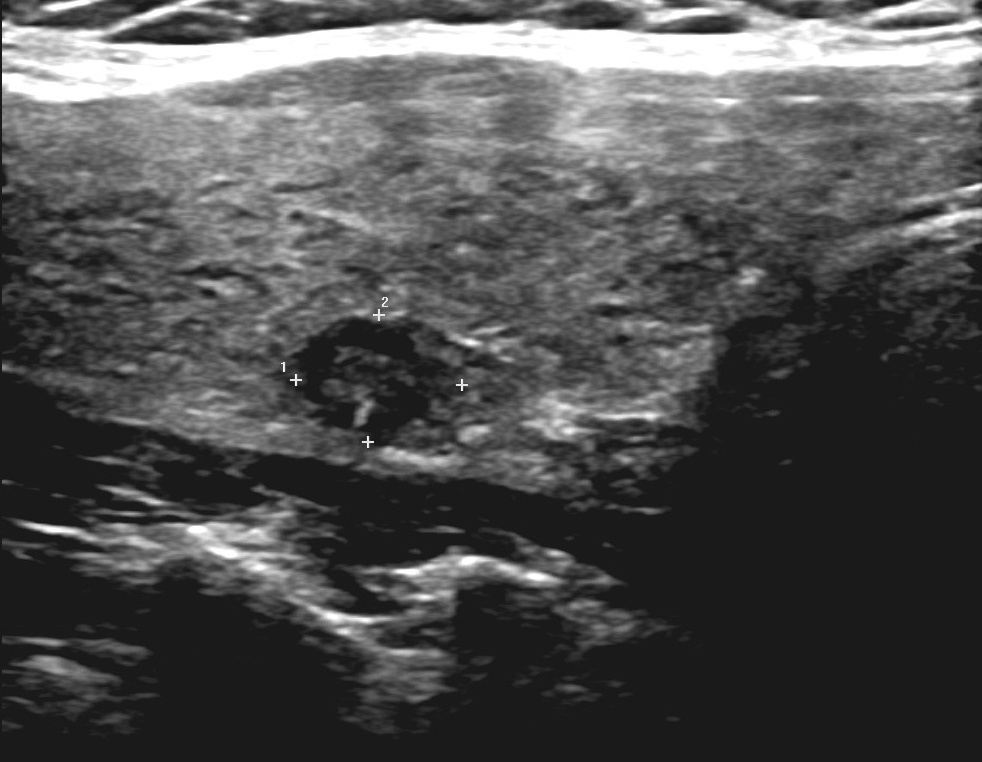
B-mode thyroid ultrasound.
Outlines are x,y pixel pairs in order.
Ultrasound: There is a thyroid nodule at [290,346,283,374,289,407,313,426,374,450,414,445,445,435,464,420,475,393,473,367,461,349,401,318,348,318].
Biopsy: malignant.